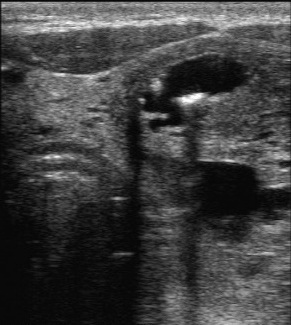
Still image from a thyroid ultrasound examination.
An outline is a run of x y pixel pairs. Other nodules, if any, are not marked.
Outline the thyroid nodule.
251 78 247 69 239 61 222 54 200 52 173 64 161 75 150 76 145 83 159 95 186 105 205 102 233 92
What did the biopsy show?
It was benign on biopsy.